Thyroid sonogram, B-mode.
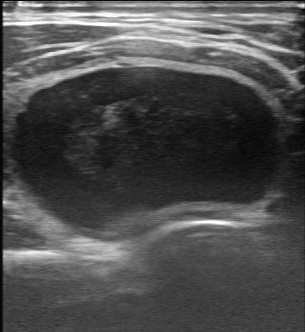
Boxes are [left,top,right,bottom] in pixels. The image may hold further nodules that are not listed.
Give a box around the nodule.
[7,56,295,241]
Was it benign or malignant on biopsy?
It was benign on biopsy.